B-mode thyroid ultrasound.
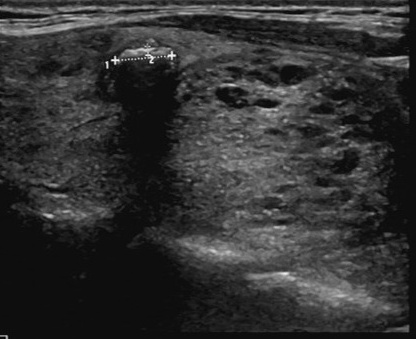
Calipers have been placed.
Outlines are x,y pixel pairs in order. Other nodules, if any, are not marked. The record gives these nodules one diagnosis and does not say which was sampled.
There are two marked nodules (left to right): [114,52,116,66,127,67,160,65,177,58,170,43,145,39,135,39,124,43]; [182,80,183,250,363,285,396,248,406,191,394,101,351,65,217,60]. The diagnosis recorded for this image is benign.